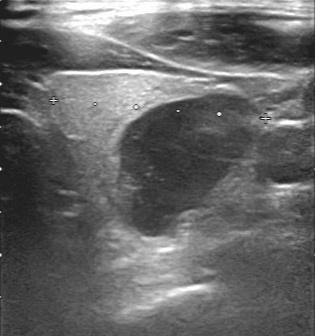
B-mode ultrasound of the thyroid.
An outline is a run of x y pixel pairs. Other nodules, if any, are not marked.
A focal thyroid nodule is seen at 249 100 223 88 149 107 129 125 119 145 118 204 137 233 168 231 213 194 241 164 252 145 257 122. Cytology from needle biopsy was benign.